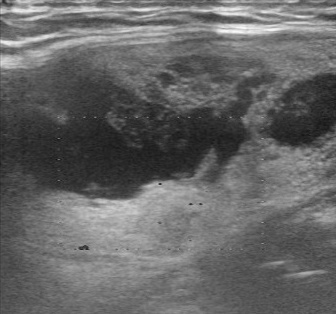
Grey-scale thyroid ultrasound image.
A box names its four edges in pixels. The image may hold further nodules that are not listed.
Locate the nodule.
left=2, top=52, right=336, bottom=211
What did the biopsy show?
Benign.